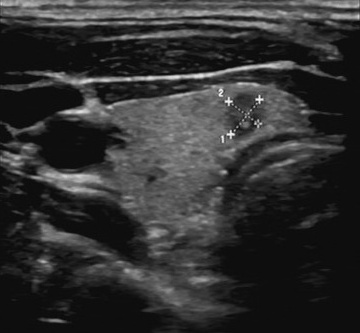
Neck ultrasound showing the thyroid, grey scale.
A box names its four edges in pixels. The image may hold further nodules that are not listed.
Biopsy-proven benign nodule at left=221, top=90, right=268, bottom=141. It spans about an eighth of the image width.